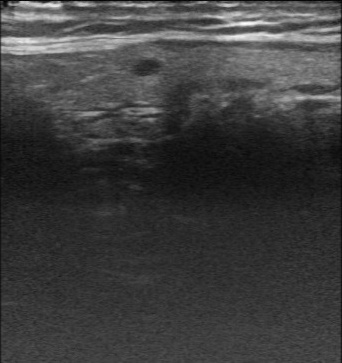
Still image from a thyroid ultrasound examination.
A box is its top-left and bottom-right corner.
Benign nodule: (130, 57), (157, 75).